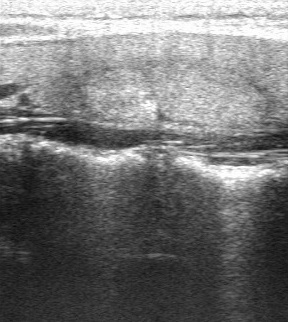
Neck ultrasound showing the thyroid, grey scale.
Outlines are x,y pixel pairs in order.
Finding: The nodule is at [85,83,86,100,94,115,131,126,251,128,266,113,267,97,250,74,224,63,196,57,133,58,94,71].
Biopsy outcome: benign.